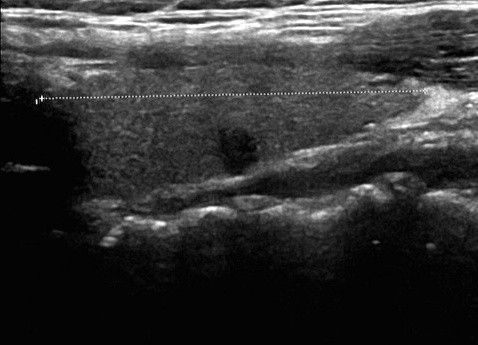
Still image from a thyroid ultrasound examination.
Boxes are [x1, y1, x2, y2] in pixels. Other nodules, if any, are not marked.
{"nodules": [{"box": [215, 127, 260, 175]}], "biopsy": "malignant"}